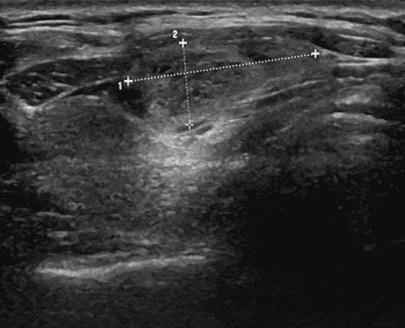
Still image from a thyroid ultrasound examination.
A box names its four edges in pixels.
Ultrasound: The nodule is at left=118, top=31, right=337, bottom=121. Its width is about half of the image's.
Biopsy: benign.